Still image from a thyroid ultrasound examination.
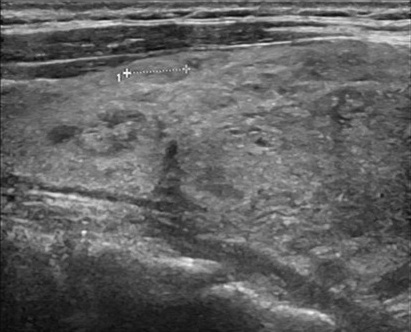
The image carries calipers.
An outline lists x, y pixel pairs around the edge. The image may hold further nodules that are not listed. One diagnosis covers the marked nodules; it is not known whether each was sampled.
Findings: There are two marked nodules (left to right): [51, 127, 56, 141, 67, 147, 87, 149, 101, 154, 119, 154, 130, 149, 138, 135, 140, 119, 125, 112, 77, 111, 71, 112, 53, 122]; [120, 76, 128, 86, 141, 88, 163, 88, 183, 83, 192, 79, 195, 66, 191, 61, 179, 55, 144, 55, 130, 58, 122, 62].
Recorded diagnosis: benign, recorded for the image as a whole.